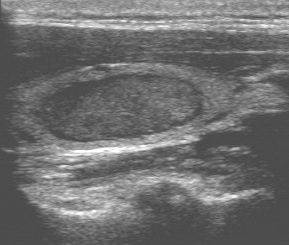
Thyroid sonogram, B-mode.
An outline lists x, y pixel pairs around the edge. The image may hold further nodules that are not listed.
{"nodules": [{"outline": [204, 89, 197, 78, 182, 74, 121, 72, 89, 80, 73, 80, 50, 92, 37, 113, 47, 129, 68, 138, 126, 141, 158, 134, 189, 121, 203, 110]}], "biopsy": "benign"}